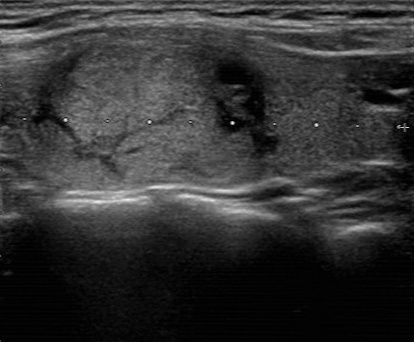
Grey-scale thyroid ultrasound image.
Calipers are visible.
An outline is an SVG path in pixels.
Finding: There is a thyroid nodule at M42 77L32 125L47 118L70 143L73 161L92 163L113 181L180 174L233 184L256 181L278 151L279 138L268 135L271 84L248 53L205 42L97 39L55 56Z. It spans about three fifths of the image width.
Biopsy outcome: benign.